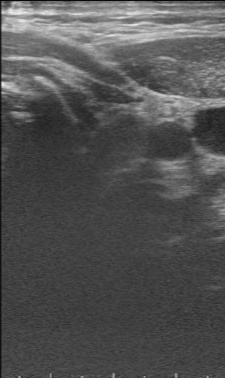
Grey-scale thyroid ultrasound image.
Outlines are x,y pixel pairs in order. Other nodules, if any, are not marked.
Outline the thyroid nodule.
[71,75,71,82,86,96,97,102,111,105,130,106,138,105,146,101,145,96,132,95,123,87,113,85,88,75]
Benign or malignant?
Malignant.